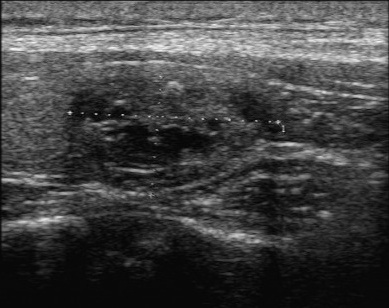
B-mode ultrasound of the thyroid.
Calipers have been placed.
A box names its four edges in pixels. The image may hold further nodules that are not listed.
nodule: left=65, top=63, right=268, bottom=197
biopsy: benign